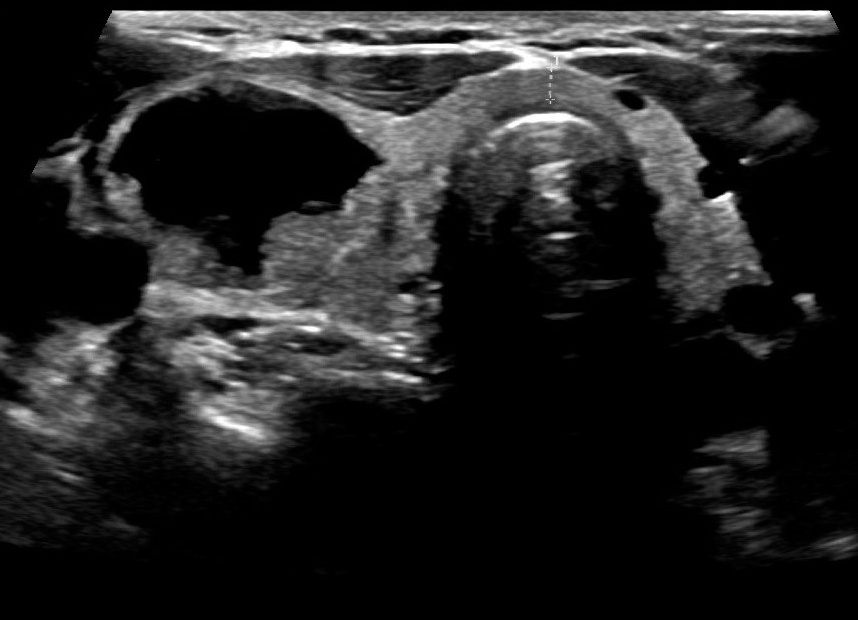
Still image from a thyroid ultrasound examination.
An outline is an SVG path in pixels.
Finding: Thyroid nodule: M106 130L100 173L110 217L149 261L194 284L293 288L329 279L384 240L401 208L400 174L386 148L333 114L274 91L218 79L186 83L125 108Z.
Biopsy outcome: benign.